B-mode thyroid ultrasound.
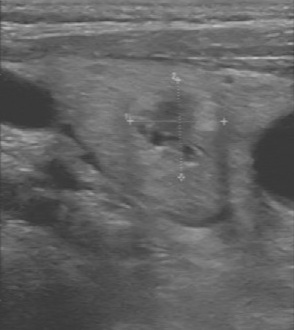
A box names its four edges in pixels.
The nodule is at left=122, top=79, right=228, bottom=168. Needle biopsy: benign.